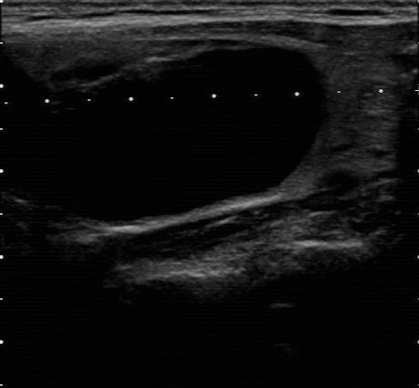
Thyroid sonogram, B-mode.
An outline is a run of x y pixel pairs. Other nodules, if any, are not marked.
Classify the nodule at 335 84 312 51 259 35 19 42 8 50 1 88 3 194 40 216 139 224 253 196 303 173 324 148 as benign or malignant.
Benign on needle biopsy.